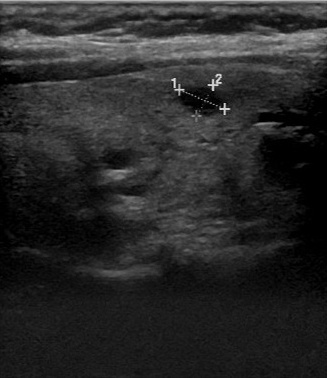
Still image from a thyroid ultrasound examination.
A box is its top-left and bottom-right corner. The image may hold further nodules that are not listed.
Nodule: (171, 79), (227, 121)
Biopsy result: benign